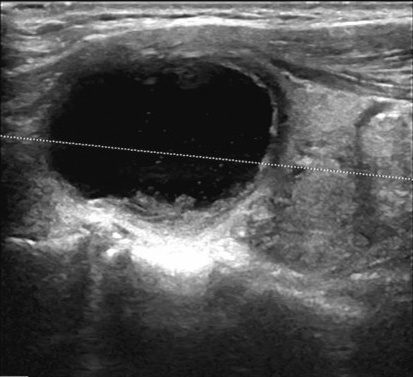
B-mode thyroid ultrasound.
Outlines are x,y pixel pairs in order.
Ultrasound: There is a thyroid nodule at [74,66,53,90,33,142,49,178,79,198,121,207,169,235,190,234,225,215,268,173,278,153,284,120,280,87,258,65,221,56,126,52,95,56].
Biopsy: benign.